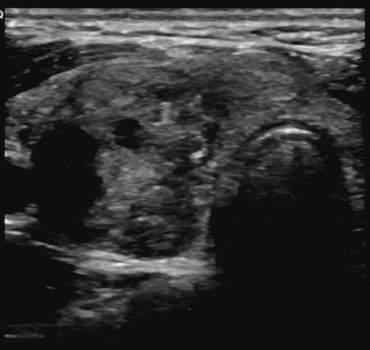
Neck ultrasound showing the thyroid, grey scale.
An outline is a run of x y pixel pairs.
nodule: 21 89 11 104 6 141 8 213 21 234 48 246 141 258 196 253 209 209 214 115 200 81 144 63 77 66
biopsy: benign